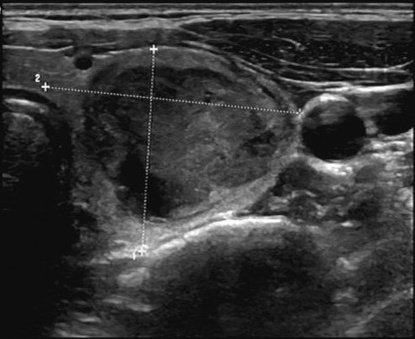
B-mode ultrasound of the thyroid.
Calipers have been placed.
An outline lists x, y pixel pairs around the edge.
nodule: [222, 66, 184, 62, 123, 68, 101, 83, 86, 102, 91, 150, 104, 186, 139, 216, 176, 212, 239, 190, 265, 176, 276, 162, 282, 141, 262, 102]
biopsy: benign